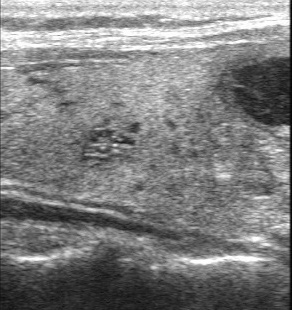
Still image from a thyroid ultrasound examination.
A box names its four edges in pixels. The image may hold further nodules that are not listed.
A focal thyroid nodule is seen at left=210, top=54, right=291, bottom=129. Biopsy result: benign.